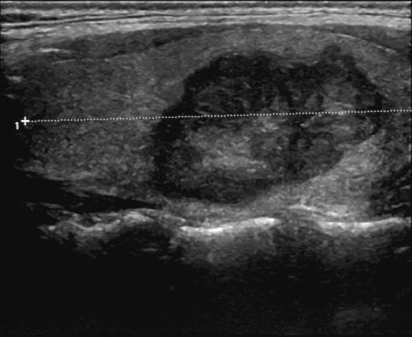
Grey-scale thyroid ultrasound image.
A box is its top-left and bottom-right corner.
A nodule is marked at (148, 47), (390, 207). Cytology from needle biopsy was malignant.